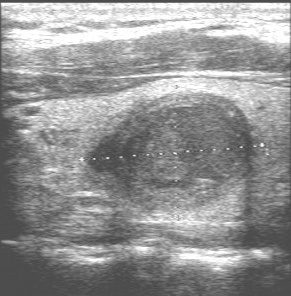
Grey-scale thyroid ultrasound image.
Calipers have been placed.
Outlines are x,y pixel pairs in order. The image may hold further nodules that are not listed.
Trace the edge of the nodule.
[244,115,230,101,204,90,182,88,155,97,120,119,90,145,88,180,99,193,126,212,156,219,181,218,243,176,251,151,250,127]
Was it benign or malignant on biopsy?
Needle biopsy: benign.